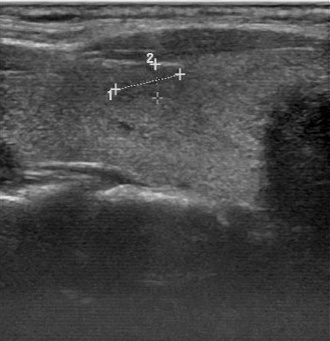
Thyroid sonogram, B-mode.
Calipers have been placed.
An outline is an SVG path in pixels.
Ultrasound: A focal thyroid nodule is seen at M182 67L149 61L122 67L112 80L113 93L122 102L148 103L167 101L174 98L184 84V73Z. Its width is about a fifth of the image's.
Biopsy: benign.